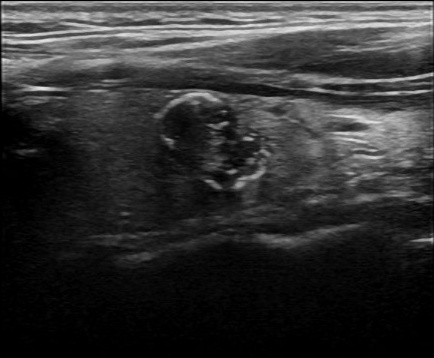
B-mode thyroid ultrasound.
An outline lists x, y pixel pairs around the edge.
nodule: [155, 108, 152, 119, 156, 140, 188, 175, 213, 190, 234, 191, 262, 175, 275, 162, 281, 150, 279, 143, 263, 129, 239, 122, 227, 94, 191, 90]
biopsy: malignant